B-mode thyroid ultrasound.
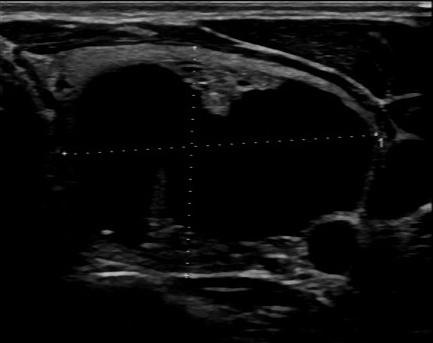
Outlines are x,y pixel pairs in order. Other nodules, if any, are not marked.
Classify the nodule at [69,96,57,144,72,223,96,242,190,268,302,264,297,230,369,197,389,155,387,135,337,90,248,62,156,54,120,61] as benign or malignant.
It was benign on biopsy.